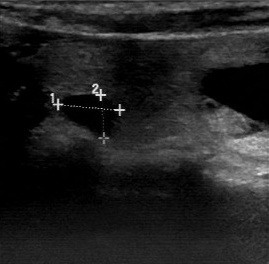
Neck ultrasound showing the thyroid, grey scale.
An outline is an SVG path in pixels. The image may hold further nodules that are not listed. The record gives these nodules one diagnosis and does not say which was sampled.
A lobed area that may be several touching nodules is marked at M269 163V62L230 58L179 70H69L48 77L49 99L56 114L104 145L137 146L186 137Z. One diagnosis is recorded for this image: benign.